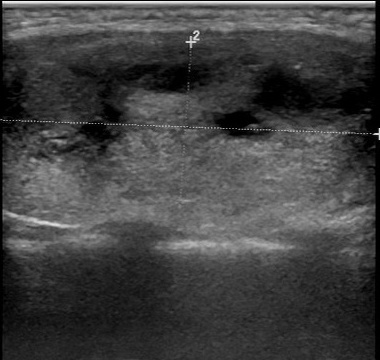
B-mode thyroid ultrasound.
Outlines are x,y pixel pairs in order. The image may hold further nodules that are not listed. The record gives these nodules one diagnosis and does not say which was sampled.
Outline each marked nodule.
One lobed outline is marked, which may hold touching nodules: [0,57,0,137,56,158,99,197,162,195,264,139,325,150,379,173,378,48,304,61,203,48,169,55,131,43,53,58].
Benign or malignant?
The diagnosis recorded for this image is benign.